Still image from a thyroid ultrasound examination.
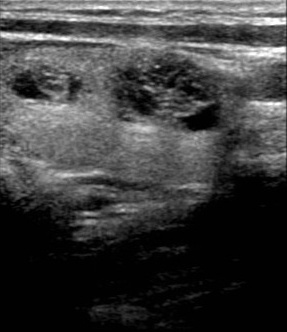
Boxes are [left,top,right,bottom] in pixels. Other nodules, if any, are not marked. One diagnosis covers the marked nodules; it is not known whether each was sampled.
Two nodules are marked, from left to right: [10,61,84,107]; [99,44,232,135]. One diagnosis is recorded for this image: benign.